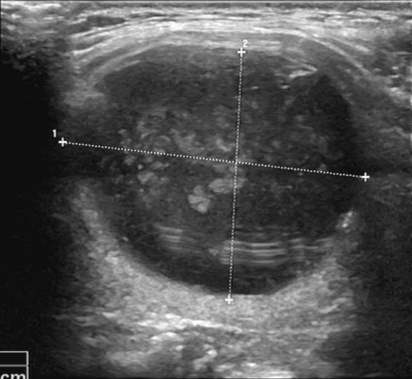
B-mode ultrasound of the thyroid.
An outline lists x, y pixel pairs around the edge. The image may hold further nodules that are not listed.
{"nodules": [{"outline": [68, 87, 55, 127, 64, 159, 117, 249, 155, 278, 210, 296, 270, 298, 309, 280, 343, 238, 367, 178, 365, 133, 343, 81, 310, 54, 154, 44, 95, 64]}], "biopsy": "benign"}